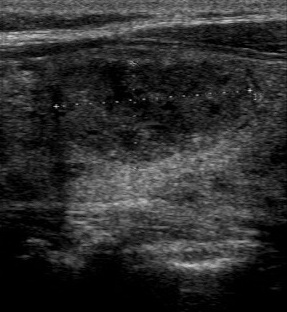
Neck ultrasound showing the thyroid, grey scale.
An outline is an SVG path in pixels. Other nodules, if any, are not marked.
The nodule is at M57 75L58 130L81 153L117 167L141 170L175 161L252 131L269 111V89L261 75L229 63L111 60L80 54L66 59Z. Benign on needle biopsy.